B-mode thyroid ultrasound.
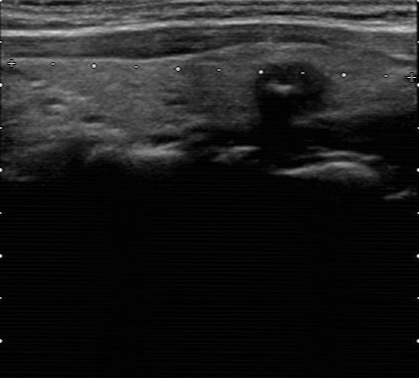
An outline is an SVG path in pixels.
Biopsy-proven malignant nodule at M258 70L254 81L257 99L277 109L306 111L318 102L326 89V78L323 70L313 63L302 61L270 63Z. Its width is about a sixth of the image's.